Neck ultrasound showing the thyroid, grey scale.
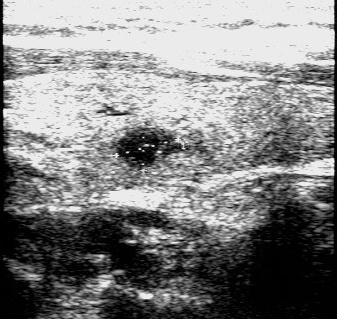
Calipers are visible.
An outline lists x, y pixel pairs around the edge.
Findings: There is a thyroid nodule at [117, 158, 120, 164, 134, 172, 146, 172, 152, 168, 165, 163, 183, 149, 178, 139, 171, 137, 154, 127, 138, 126, 132, 129, 119, 143]. Its width is about a fifth of the image's.
Cytology: benign.